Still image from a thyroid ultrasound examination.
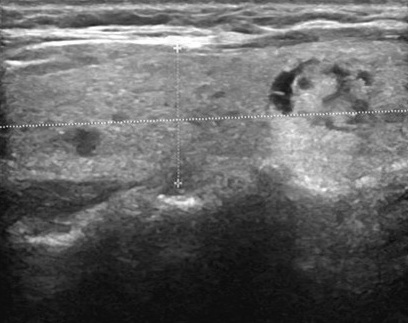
Calipers are visible.
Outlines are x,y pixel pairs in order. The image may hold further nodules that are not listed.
There is a thyroid nodule at [277,73,272,85,274,102,279,111,295,119,337,128,351,128,362,122,371,108,372,83,369,75,363,69,349,63,323,57,304,57,289,63]. It spans about a quarter of the image width. It was benign on biopsy.